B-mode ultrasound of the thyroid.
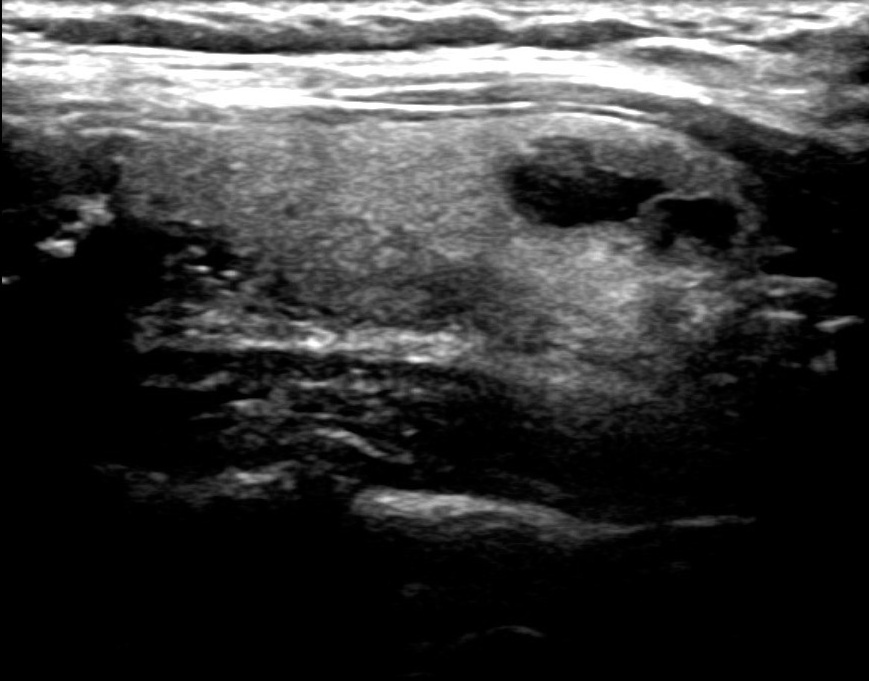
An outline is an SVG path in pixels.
Finding: A focal thyroid nodule is seen at M489 157L496 197L513 216L535 227L591 236L604 253L636 264L724 272L754 235L761 209V187L750 169L714 149H684L669 137L537 133L501 145Z. Its width is about a third of the image's.
Biopsy outcome: benign.